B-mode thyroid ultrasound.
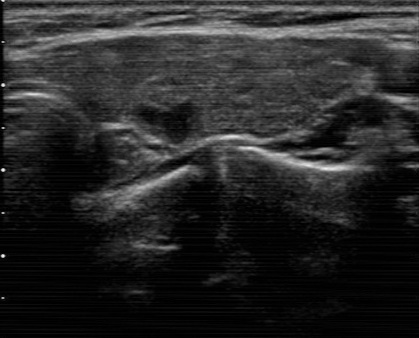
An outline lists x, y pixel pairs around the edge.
The nodule is at [199, 106, 189, 101, 176, 108, 159, 109, 142, 102, 131, 105, 128, 114, 140, 126, 155, 131, 162, 141, 174, 147, 184, 141, 195, 120]. Biopsy result: malignant.